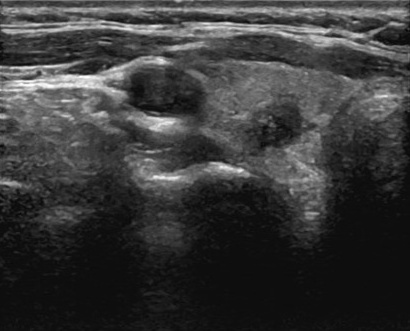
Thyroid sonogram, B-mode.
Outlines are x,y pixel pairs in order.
A thyroid nodule, malignant on biopsy, at [307,95,283,85,271,86,265,101,258,106,247,108,240,127,243,155,252,159,269,161,283,157,290,148,302,144,303,138,317,126,301,115,307,105].